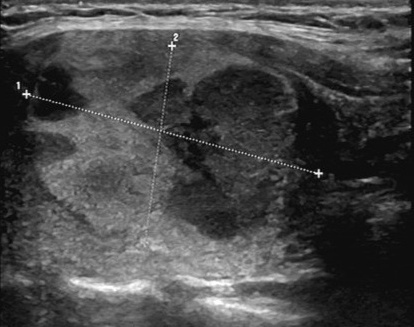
Neck ultrasound showing the thyroid, grey scale.
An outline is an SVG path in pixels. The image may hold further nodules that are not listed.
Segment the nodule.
M23 93L24 143L47 195L105 238L184 253H251L296 236L318 216L332 162L325 116L303 81L237 44L186 33L77 35L45 56Z
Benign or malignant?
Benign.